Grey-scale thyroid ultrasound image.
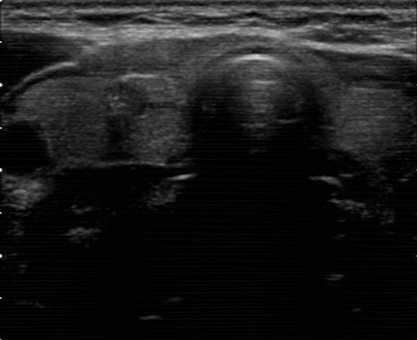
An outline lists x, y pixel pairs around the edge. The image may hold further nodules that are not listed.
{"nodules": [{"outline": [133, 77, 119, 83, 113, 92, 108, 106, 109, 122, 117, 140, 131, 154, 144, 161, 162, 164, 179, 154, 188, 139, 188, 114, 184, 92, 174, 78, 159, 75]}], "biopsy": "malignant"}